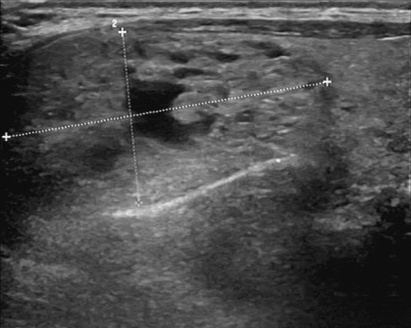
Thyroid sonogram, B-mode.
Calipers are visible.
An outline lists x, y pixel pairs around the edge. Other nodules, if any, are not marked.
Benign nodule (needle biopsy): [1, 159, 28, 190, 55, 199, 155, 199, 304, 145, 323, 119, 327, 83, 312, 62, 219, 25, 68, 32, 13, 63, 0, 102]. It spans about three quarters of the image width.